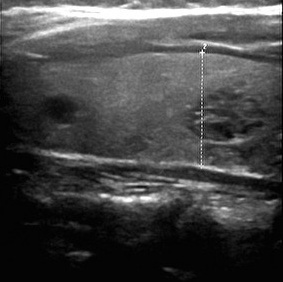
Still image from a thyroid ultrasound examination.
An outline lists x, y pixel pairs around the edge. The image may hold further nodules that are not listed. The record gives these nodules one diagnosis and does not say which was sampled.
{"nodules": [{"outline": [37, 108, 42, 118, 47, 123, 56, 125, 61, 128, 79, 127, 88, 122, 94, 115, 94, 110, 89, 103, 79, 98, 59, 93, 49, 93, 46, 95]}, {"outline": [193, 95, 182, 114, 184, 131, 193, 142, 203, 149, 210, 162, 218, 166, 251, 167, 263, 161, 270, 144, 271, 121, 269, 110, 258, 92, 252, 88, 235, 84, 220, 88, 209, 88]}], "recorded_diagnosis": "benign"}